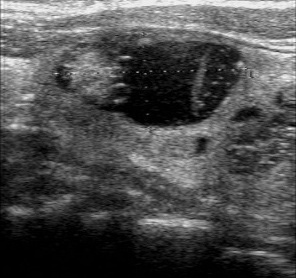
B-mode thyroid ultrasound.
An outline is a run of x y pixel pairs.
Findings: A nodule is marked at 48 72 50 83 75 104 134 129 170 133 193 127 227 106 242 88 248 64 241 46 222 33 119 25 70 32 59 38 51 49.
Cytology: benign.